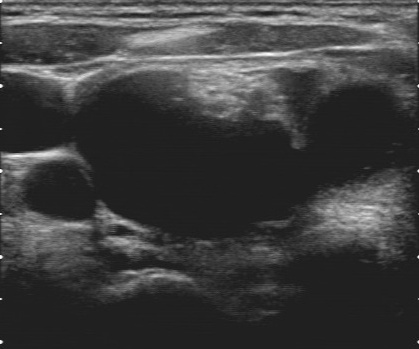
Thyroid sonogram, B-mode.
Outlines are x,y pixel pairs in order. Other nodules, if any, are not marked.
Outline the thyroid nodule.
[401,88,387,66,337,49,101,63,72,88,69,127,101,195,130,223,194,239,271,239,320,223,397,174,410,141]
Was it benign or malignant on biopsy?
Benign on needle biopsy.